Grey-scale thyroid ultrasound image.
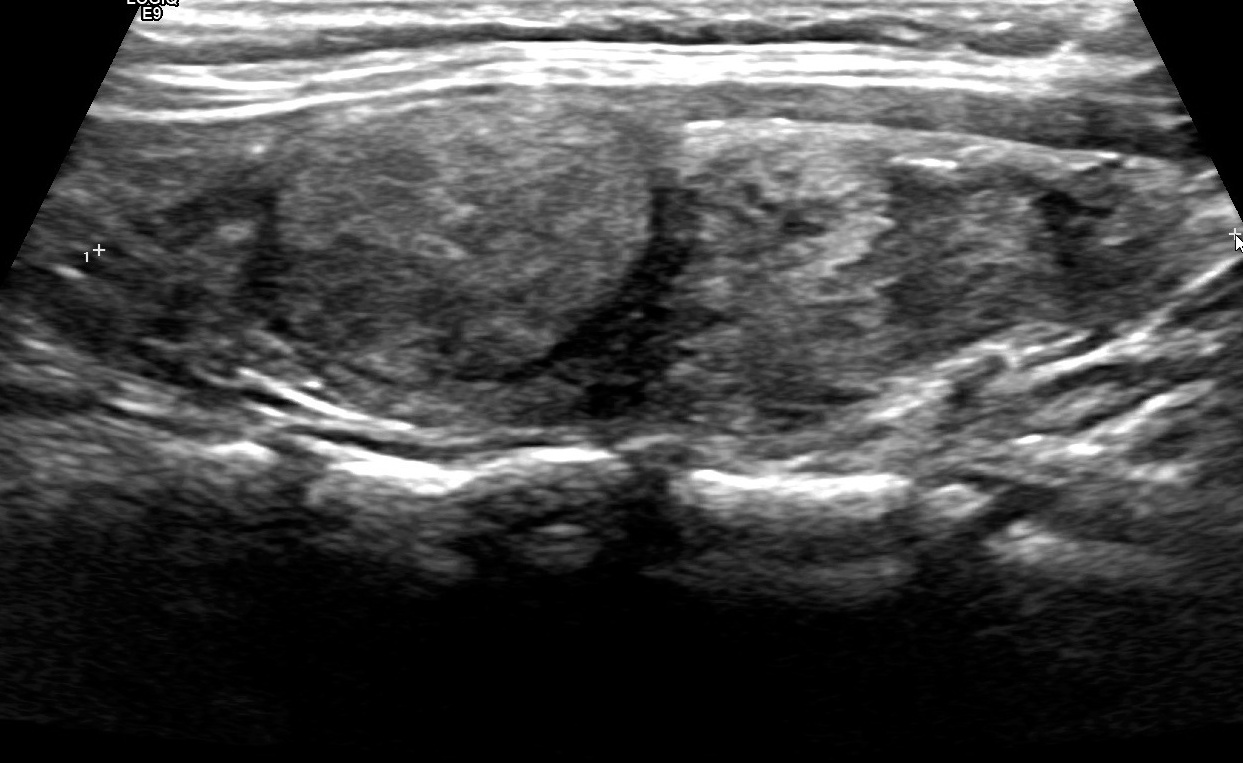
Calipers have been placed.
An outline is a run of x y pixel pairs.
nodule: 625 128 557 98 349 113 302 137 255 183 232 269 298 353 451 375 575 331 640 234
biopsy: benign